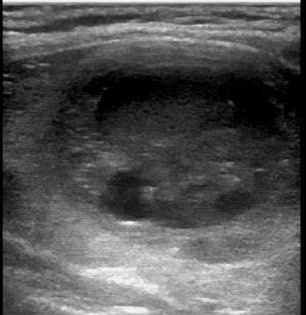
B-mode ultrasound of the thyroid.
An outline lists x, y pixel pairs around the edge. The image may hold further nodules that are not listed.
Biopsy-proven benign nodule at [278, 93, 262, 77, 242, 71, 122, 70, 93, 76, 75, 87, 63, 112, 68, 186, 92, 207, 120, 219, 177, 227, 213, 224, 253, 209, 272, 190, 286, 150, 286, 114]. It spans about three quarters of the image width.